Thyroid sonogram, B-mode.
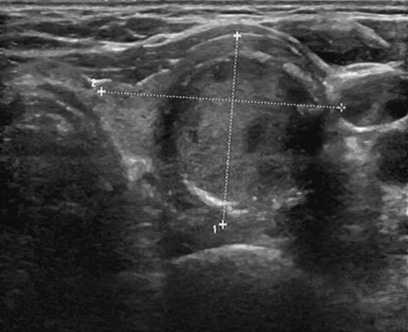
Calipers are visible.
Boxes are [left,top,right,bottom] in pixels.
A focal thyroid nodule is seen at [150,48,331,229]. Malignant on needle biopsy.